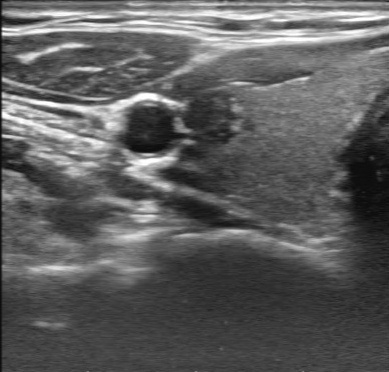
Still image from a thyroid ultrasound examination.
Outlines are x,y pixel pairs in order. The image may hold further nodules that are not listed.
nodule: [179,113,180,122,187,134,206,147,221,146,239,135,255,132,256,125,247,113,246,105,242,97,231,88,198,89,193,91,187,97,184,108]
biopsy: malignant